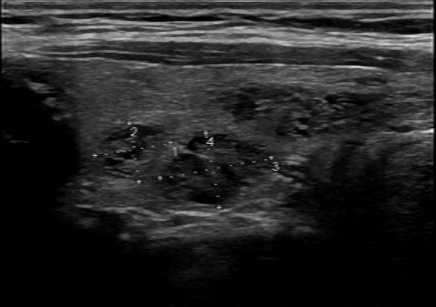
B-mode ultrasound of the thyroid.
Calipers have been placed.
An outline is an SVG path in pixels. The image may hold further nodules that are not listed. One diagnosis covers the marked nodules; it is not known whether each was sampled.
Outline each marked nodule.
Two areas are marked as nodules, from left to right: M94 154L102 170L138 176L142 188L171 206L196 211L220 210L244 202L258 191L270 172V159L264 147L228 132L199 131L171 146L166 131L153 125L133 124L105 134L96 143Z (lobed; may hold touching nodules); M436 101L431 87L405 76L352 77L308 85L238 80L218 86L211 97L214 107L227 117L282 140L344 131L393 130L422 116Z.
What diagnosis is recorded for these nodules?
The diagnosis recorded for this image is benign.